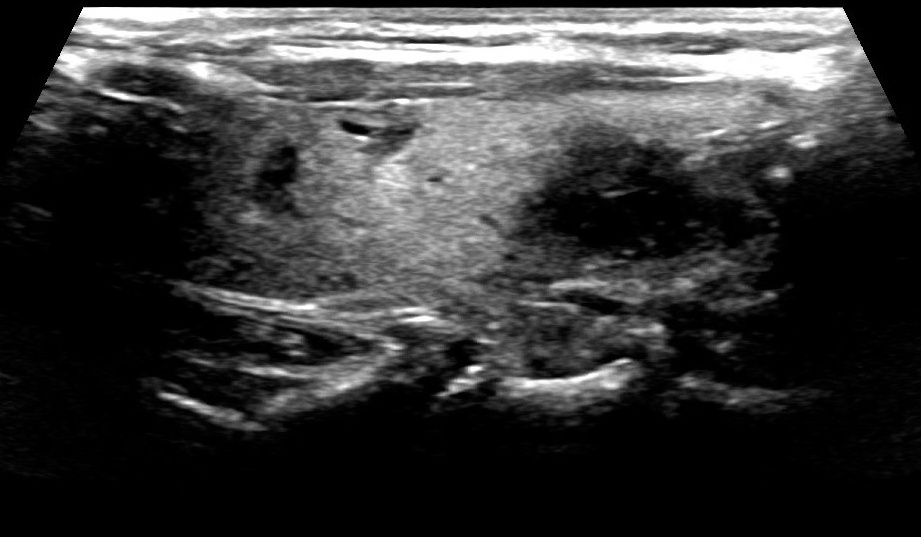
B-mode thyroid ultrasound.
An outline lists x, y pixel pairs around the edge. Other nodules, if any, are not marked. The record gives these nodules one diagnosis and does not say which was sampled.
There are two marked nodules (left to right): [286, 134, 270, 136, 267, 151, 245, 186, 228, 194, 254, 203, 278, 216, 298, 204, 288, 189, 298, 186, 301, 160, 295, 145]; [479, 218, 508, 240, 541, 254, 622, 267, 704, 258, 780, 232, 750, 203, 698, 184, 684, 165, 692, 150, 660, 136, 641, 139, 588, 115, 552, 132, 560, 146, 542, 169]. One diagnosis is recorded for this image: benign.